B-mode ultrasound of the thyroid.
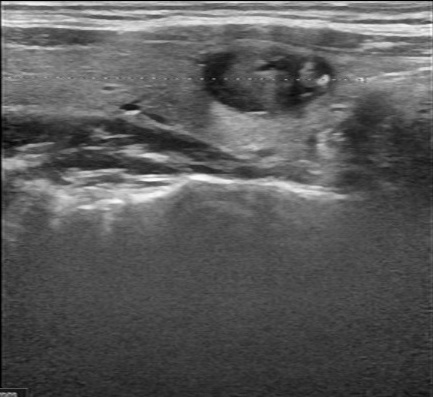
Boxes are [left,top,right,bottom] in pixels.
Ultrasound: There is a thyroid nodule at [200,48,334,116].
Biopsy: benign.